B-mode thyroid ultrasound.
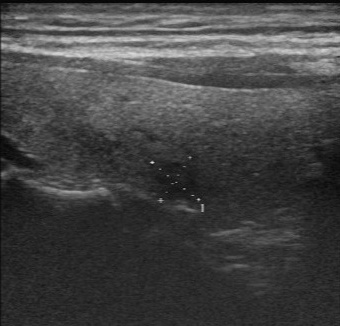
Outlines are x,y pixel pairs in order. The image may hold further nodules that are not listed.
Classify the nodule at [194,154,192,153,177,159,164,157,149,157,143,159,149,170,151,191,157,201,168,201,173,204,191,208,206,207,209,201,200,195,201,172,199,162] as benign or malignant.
Benign.